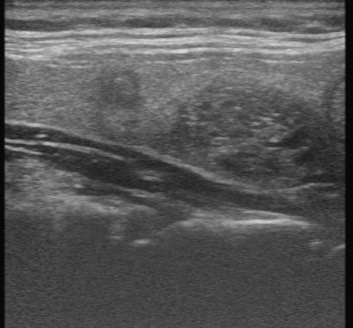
B-mode ultrasound of the thyroid.
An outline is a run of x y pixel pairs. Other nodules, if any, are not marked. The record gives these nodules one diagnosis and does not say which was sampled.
Ultrasound: There are two marked nodules (left to right): 107 68 101 75 100 94 106 100 123 108 129 109 137 105 138 95 133 71 123 66; 175 106 176 150 191 166 237 184 276 191 324 184 333 177 333 149 327 128 306 101 281 81 247 78 208 86 187 94.
Diagnosis: benign, recorded for the image as a whole.